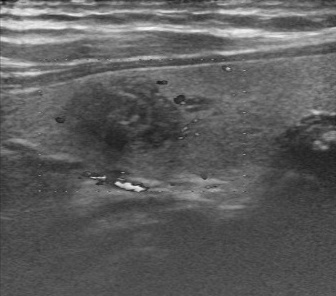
Grey-scale thyroid ultrasound image.
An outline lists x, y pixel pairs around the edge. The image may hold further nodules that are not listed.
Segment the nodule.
[60, 105, 60, 121, 72, 133, 95, 149, 112, 156, 134, 156, 157, 151, 178, 139, 183, 125, 174, 106, 152, 85, 131, 77, 95, 79, 80, 83, 69, 90]
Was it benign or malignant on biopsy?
Benign.